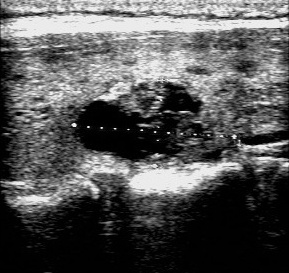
Still image from a thyroid ultrasound examination.
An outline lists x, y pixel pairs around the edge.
There is a thyroid nodule at [203, 104, 195, 95, 172, 84, 128, 85, 107, 89, 79, 104, 74, 113, 74, 139, 87, 151, 103, 157, 133, 161, 157, 161, 177, 157, 200, 135]. Its width is about two fifths of the image's. Cytology from needle biopsy was benign.